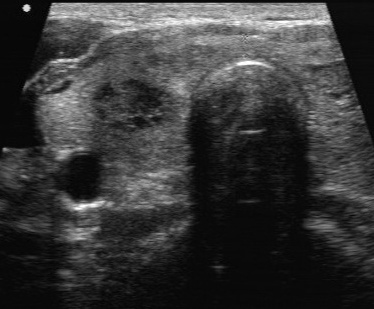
Still image from a thyroid ultrasound examination.
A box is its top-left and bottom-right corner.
A focal thyroid nodule is seen at (89, 77), (182, 133). Its width is about a quarter of the image's. Biopsy result: benign.